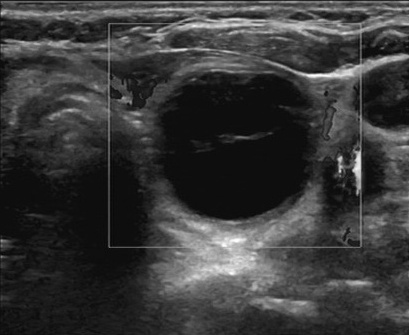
Ultrasound image of the thyroid gland.
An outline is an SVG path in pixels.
Ultrasound: The nodule is at M159 99L151 140L156 169L172 196L189 211H262L295 197L308 183L316 164V109L310 86L301 79L283 74H205L173 84Z.
Biopsy: benign.